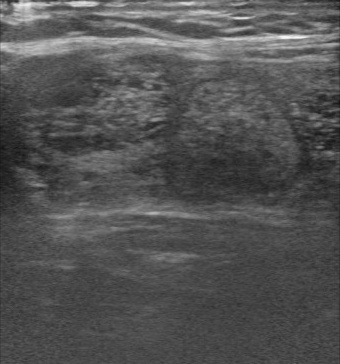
B-mode ultrasound of the thyroid.
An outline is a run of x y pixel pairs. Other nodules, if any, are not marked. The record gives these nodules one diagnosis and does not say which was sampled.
nodule: 39 121 46 147 68 157 149 139 170 113 171 184 184 198 208 206 279 201 309 178 313 165 288 90 249 70 199 76 179 101 179 82 165 66 140 56 108 62 69 79 (lobed; may hold touching nodules)
diagnosis: benign (for the image as a whole)